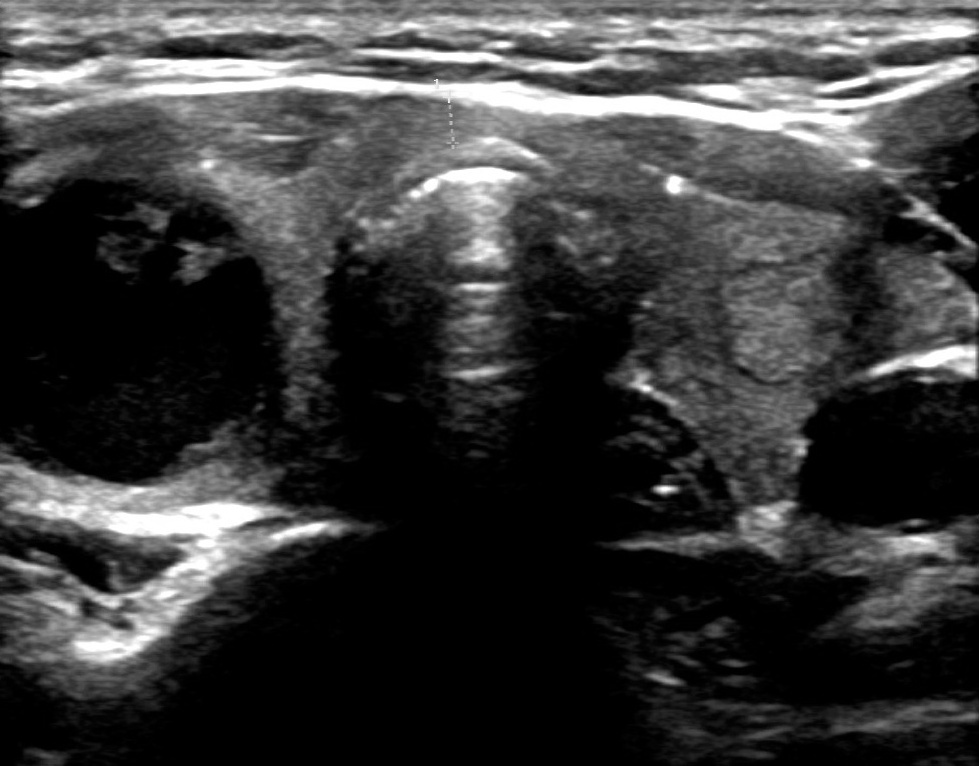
Neck ultrasound showing the thyroid, grey scale.
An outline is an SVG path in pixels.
Location: M116 128L92 140L71 168L29 186H0V440L36 473L149 484L217 465L276 400L290 363L244 204L199 173L193 149L172 134Z
Cytology: benign